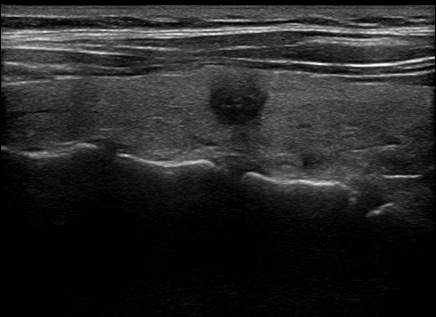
B-mode thyroid ultrasound.
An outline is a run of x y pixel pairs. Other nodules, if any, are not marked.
Ultrasound: A focal thyroid nodule is seen at 217 82 207 96 207 110 215 121 232 127 256 126 270 114 272 94 263 84 250 79 229 78.
Biopsy: malignant.